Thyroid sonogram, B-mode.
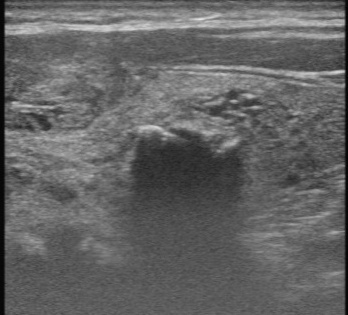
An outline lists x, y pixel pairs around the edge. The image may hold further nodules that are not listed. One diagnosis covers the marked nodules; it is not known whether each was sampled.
One lobed outline is marked, which may hold touching nodules: [306, 128, 302, 116, 289, 103, 254, 90, 232, 90, 218, 96, 217, 119, 205, 114, 142, 119, 136, 140, 139, 155, 148, 158, 227, 158, 241, 154, 241, 134, 270, 147, 291, 148, 302, 144]. The diagnosis recorded for this image is benign.